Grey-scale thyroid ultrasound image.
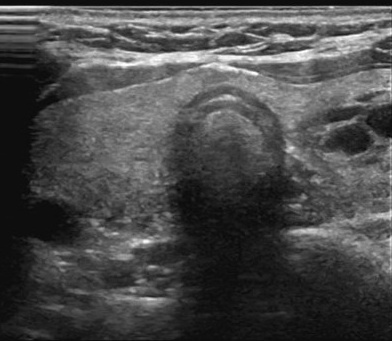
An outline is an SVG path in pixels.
A focal thyroid nodule is seen at M392 90H366L351 99L340 94L324 98L317 108L290 123L287 130L288 139L307 156L314 168L328 175L337 176L377 167L390 154Z. Needle biopsy: benign.